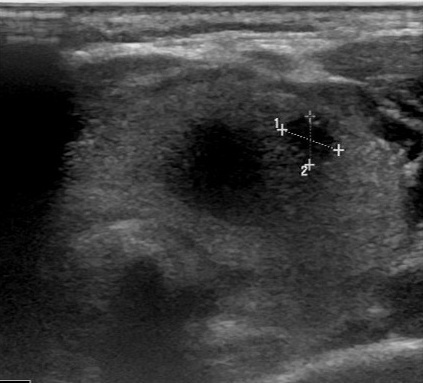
B-mode thyroid ultrasound.
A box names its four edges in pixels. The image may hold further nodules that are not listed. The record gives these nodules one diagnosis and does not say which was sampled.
Two nodules are marked, from left to right: left=159, top=114, right=283, bottom=236; left=276, top=112, right=338, bottom=166. One diagnosis is recorded for this image: benign.